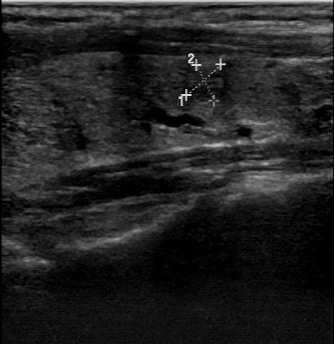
Thyroid sonogram, B-mode.
Calipers are visible.
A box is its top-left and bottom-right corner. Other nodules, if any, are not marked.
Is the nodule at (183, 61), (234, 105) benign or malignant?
Cytology from needle biopsy was benign.